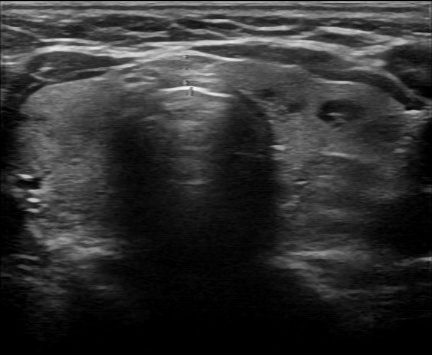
Still image from a thyroid ultrasound examination.
Calipers have been placed.
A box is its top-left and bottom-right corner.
Finding: Thyroid nodule: (318, 98), (364, 124).
Diagnosis on record: benign.